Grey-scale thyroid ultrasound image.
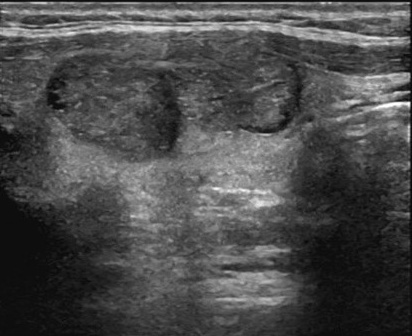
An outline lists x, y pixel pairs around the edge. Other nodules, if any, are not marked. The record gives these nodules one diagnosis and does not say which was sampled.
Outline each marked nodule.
A lobed area that may be several touching nodules is marked at [40, 93, 60, 128, 74, 139, 100, 149, 116, 163, 175, 158, 185, 131, 233, 138, 285, 134, 303, 110, 309, 69, 271, 52, 247, 56, 229, 67, 147, 67, 77, 49, 59, 57].
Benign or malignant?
The diagnosis recorded for this image is malignant.